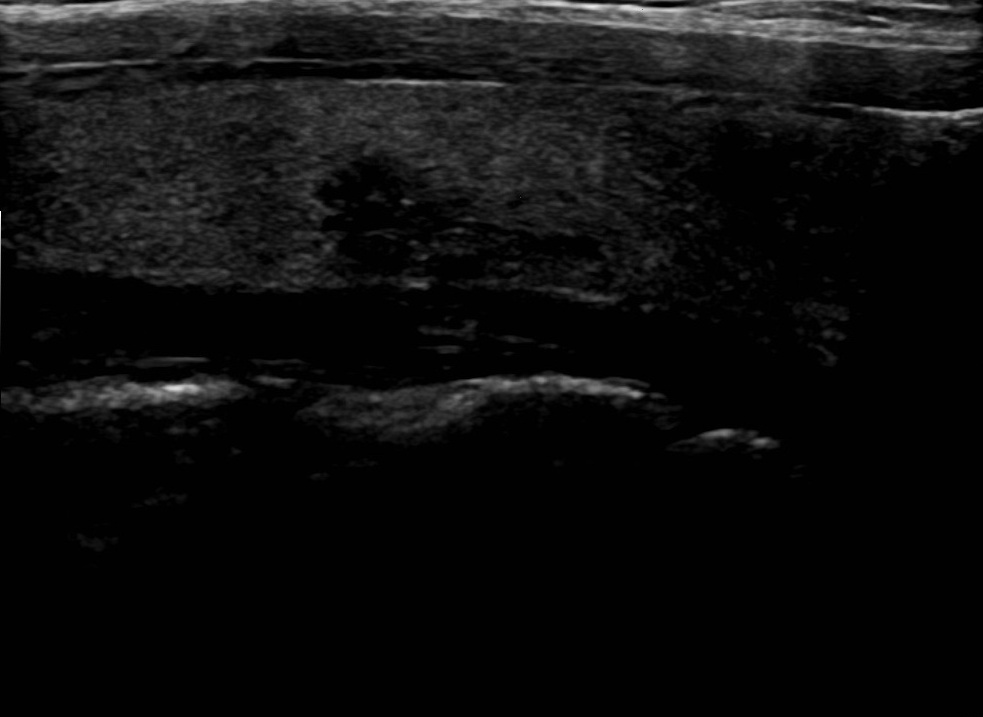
B-mode thyroid ultrasound.
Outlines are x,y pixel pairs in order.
Ultrasound: A focal thyroid nodule is seen at [317,179,314,264,358,291,613,295,637,277,639,248,622,233,618,209,568,186,506,194,471,163,415,168,366,147].
Biopsy: malignant.